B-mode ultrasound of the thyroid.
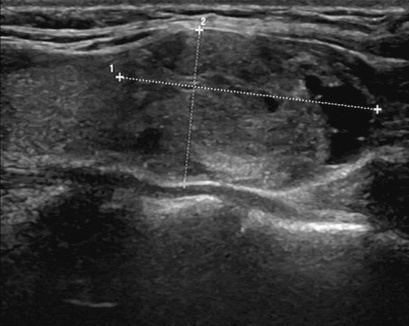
Calipers have been placed.
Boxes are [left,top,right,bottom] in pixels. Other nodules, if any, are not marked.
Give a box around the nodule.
[89,28,384,191]
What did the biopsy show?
Benign.